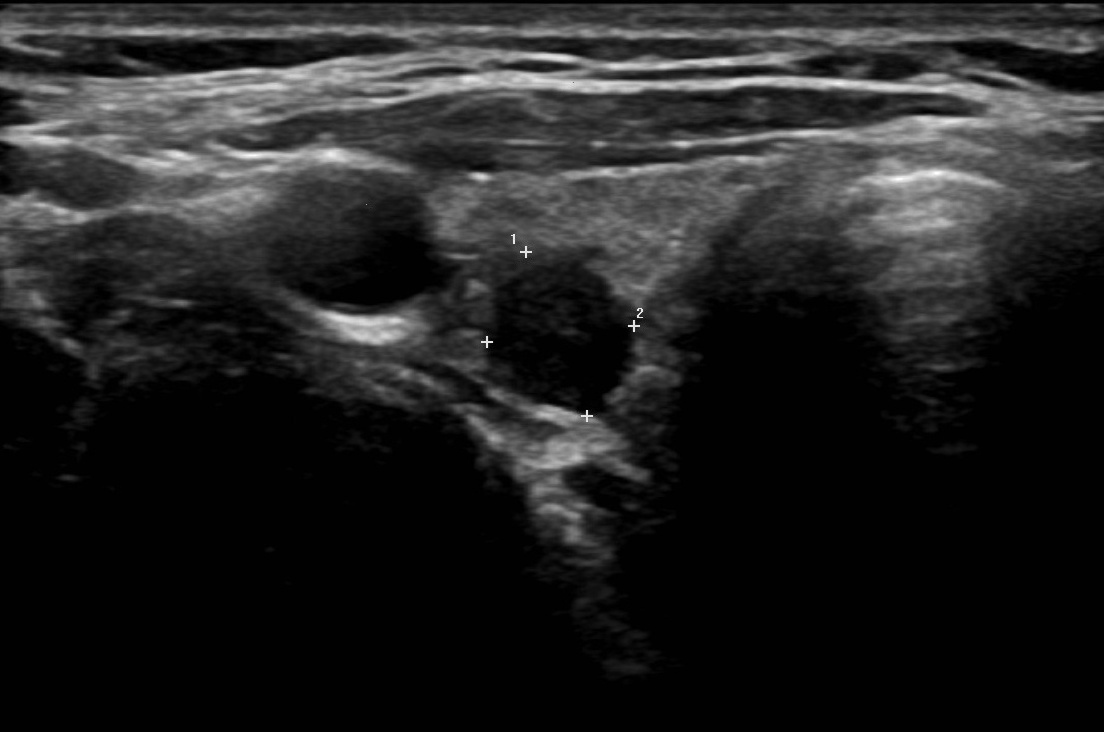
B-mode thyroid ultrasound.
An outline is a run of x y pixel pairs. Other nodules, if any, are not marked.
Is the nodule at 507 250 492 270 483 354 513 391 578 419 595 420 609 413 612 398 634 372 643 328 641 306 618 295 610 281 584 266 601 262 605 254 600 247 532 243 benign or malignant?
Benign.